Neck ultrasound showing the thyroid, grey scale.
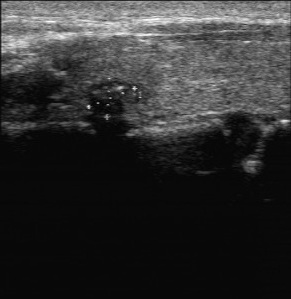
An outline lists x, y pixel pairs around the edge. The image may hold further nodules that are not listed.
{"nodules": [{"outline": [85, 105, 88, 114, 94, 121, 99, 124, 109, 124, 124, 115, 124, 107, 126, 104, 145, 103, 149, 101, 151, 88, 141, 82, 133, 81, 127, 78, 102, 76, 94, 80, 89, 86, 85, 94]}], "biopsy": "malignant"}